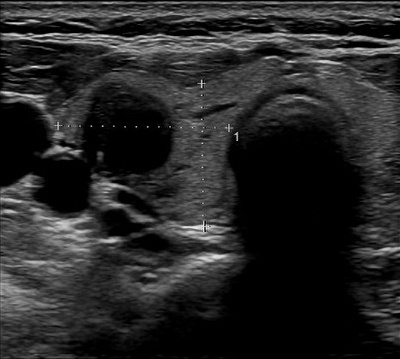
Thyroid sonogram, B-mode.
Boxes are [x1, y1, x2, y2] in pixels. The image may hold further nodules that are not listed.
Location: [79, 79, 175, 181]
Cytology: benign